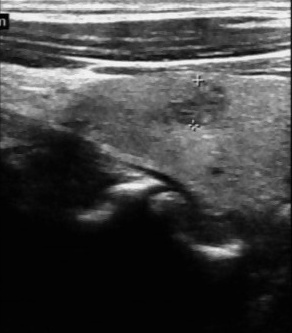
Thyroid sonogram, B-mode.
Calipers are visible.
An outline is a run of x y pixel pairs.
nodule: 174 83 167 101 167 112 175 119 191 126 210 126 225 121 230 111 231 98 225 86 219 81 196 77
biopsy: malignant